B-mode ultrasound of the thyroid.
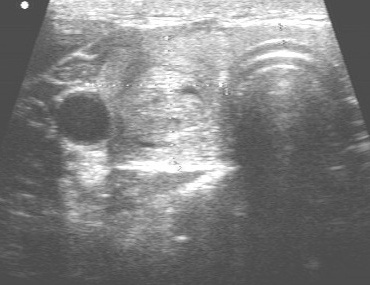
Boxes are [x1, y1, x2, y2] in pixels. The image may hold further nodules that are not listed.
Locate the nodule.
[119, 69, 215, 142]
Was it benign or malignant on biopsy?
Benign.